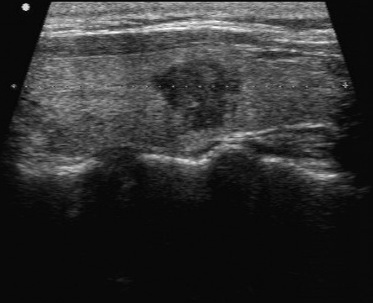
B-mode ultrasound of the thyroid.
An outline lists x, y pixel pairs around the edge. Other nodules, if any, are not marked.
{"nodules": [{"outline": [237, 64, 223, 62, 211, 56, 196, 57, 169, 65, 149, 75, 148, 82, 151, 88, 161, 96, 162, 121, 171, 139, 226, 128, 238, 116, 239, 103, 245, 86]}], "biopsy": "malignant"}